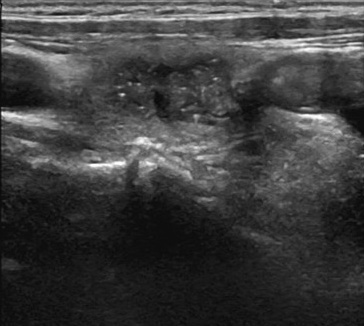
Grey-scale thyroid ultrasound image.
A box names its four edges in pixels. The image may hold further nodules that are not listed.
A nodule is marked at left=105, top=52, right=243, bottom=130. It spans about two fifths of the image width. It was benign on biopsy.